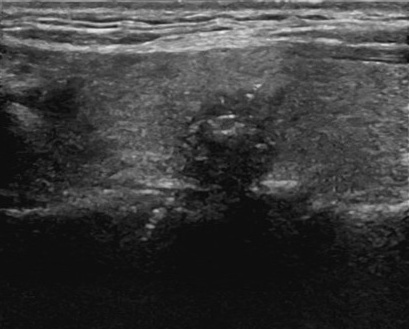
Still image from a thyroid ultrasound examination.
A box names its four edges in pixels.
A thyroid nodule, malignant on biopsy, at left=169, top=84, right=291, bottom=193.